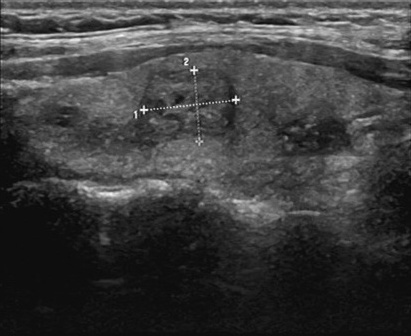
Thyroid sonogram, B-mode.
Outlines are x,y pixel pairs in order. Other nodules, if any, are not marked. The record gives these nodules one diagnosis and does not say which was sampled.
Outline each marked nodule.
Two areas are marked as nodules, from left to right: [251,131,238,111,240,95,232,74,208,61,183,69,153,67,127,119,87,113,75,93,63,88,39,102,28,128,33,140,47,143,41,157,47,165,137,175,158,172,168,144,182,137,213,142,225,158,244,157] (lobed; may hold touching nodules); [359,137,348,127,352,123,335,113,334,104,324,100,317,100,302,108,290,111,278,124,277,142,272,152,275,156,291,159,332,159,353,150].
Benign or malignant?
The diagnosis recorded for this image is malignant.